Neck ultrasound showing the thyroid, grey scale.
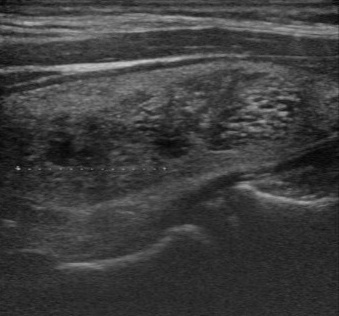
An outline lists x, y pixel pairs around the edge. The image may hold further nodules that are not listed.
Biopsy-proven benign nodule at [299, 85, 282, 70, 241, 62, 71, 79, 22, 92, 6, 107, 1, 155, 15, 185, 43, 200, 119, 199, 273, 155, 302, 119].